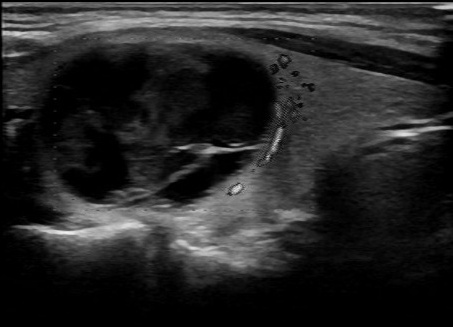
Ultrasound image of the thyroid gland.
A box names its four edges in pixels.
nodule: left=38, top=44, right=276, bottom=208
biopsy: benign